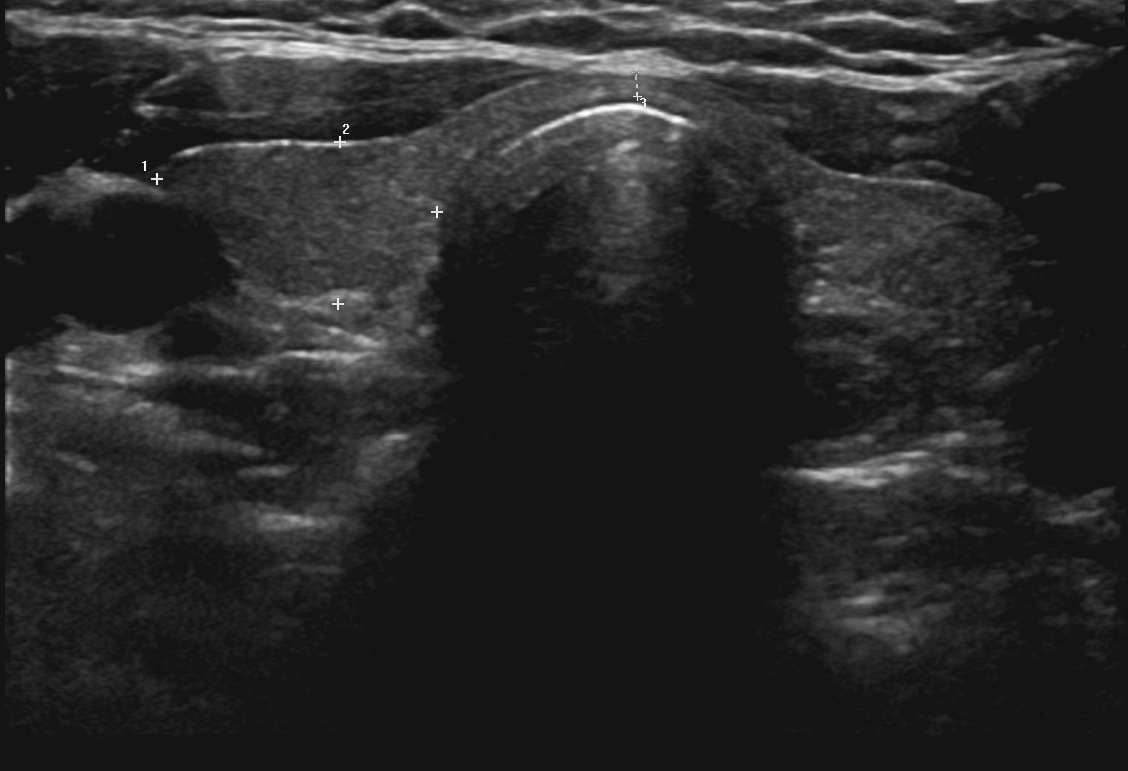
B-mode ultrasound of the thyroid.
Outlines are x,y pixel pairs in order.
Ultrasound: There is a thyroid nodule at [1007,239,991,218,974,214,946,216,923,227,901,245,885,269,880,281,880,294,895,306,915,311,950,309,976,297,995,280,1008,262].
Biopsy: benign.